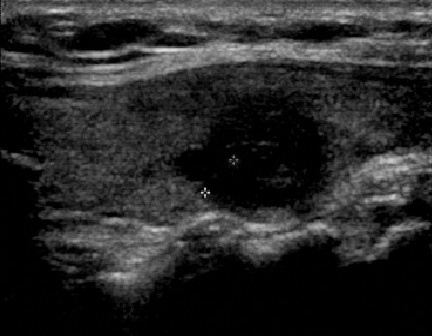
B-mode ultrasound of the thyroid.
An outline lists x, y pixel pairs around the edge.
There is a thyroid nodule at [332, 165, 328, 118, 311, 95, 288, 82, 220, 90, 195, 132, 156, 151, 202, 195, 242, 217, 269, 207, 289, 215, 310, 215]. Cytology from needle biopsy was malignant.